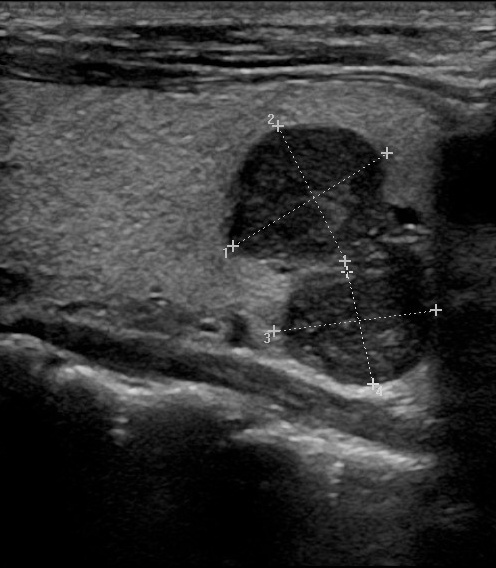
B-mode thyroid ultrasound.
The image carries calipers.
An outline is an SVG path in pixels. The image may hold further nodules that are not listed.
Ultrasound: The nodule is at M274 126L240 160L216 223L229 253L285 276L328 271L292 285L281 329L288 357L327 381L362 388L416 370L433 321L420 247L439 230L419 204L395 203L387 167L355 131L305 120Z. It spans about two fifths of the image width.
Biopsy: benign.